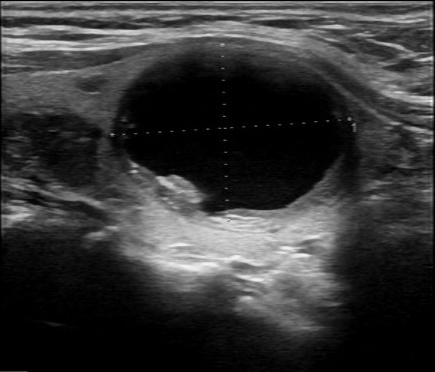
Thyroid sonogram, B-mode.
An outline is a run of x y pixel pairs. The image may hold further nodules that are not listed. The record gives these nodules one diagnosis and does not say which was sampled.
There are two marked nodules (left to right): 6 111 0 126 0 166 4 174 23 185 50 191 103 194 108 184 109 161 106 138 98 123 67 108 48 104 20 105; 125 82 110 134 115 154 133 183 170 210 240 224 297 213 329 194 352 158 353 116 343 92 330 76 282 50 246 42 187 46 146 63. One diagnosis is recorded for this image: benign.